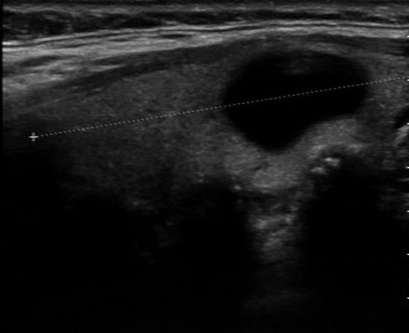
Neck ultrasound showing the thyroid, grey scale.
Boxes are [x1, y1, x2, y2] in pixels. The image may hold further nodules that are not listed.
{"nodules": [{"box": [218, 48, 374, 155]}], "biopsy": "benign"}